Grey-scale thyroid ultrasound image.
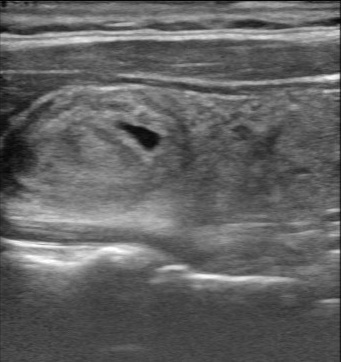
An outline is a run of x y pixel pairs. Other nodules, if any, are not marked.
Nodule: 14 132 6 148 6 181 12 192 28 201 72 214 100 215 136 208 161 193 184 170 188 157 187 135 178 119 141 95 68 96 40 108
Biopsy result: benign